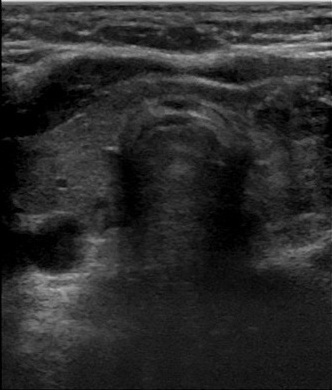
B-mode thyroid ultrasound.
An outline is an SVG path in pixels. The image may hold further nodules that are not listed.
Ultrasound: A focal thyroid nodule is seen at M332 82L322 79L261 80L249 86L243 97L241 125L260 138L278 145L293 146L304 141L326 138L332 135Z.
Biopsy: malignant.